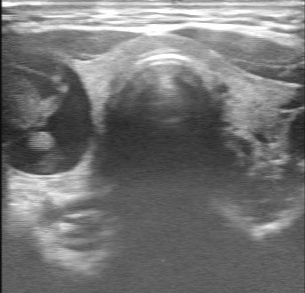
B-mode ultrasound of the thyroid.
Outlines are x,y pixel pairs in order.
nodule: [0,44,0,156,17,169,32,174,59,174,73,168,82,160,90,138,90,104,85,84,73,67,59,57,41,50]
biopsy: benign